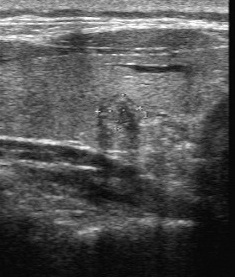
Grey-scale thyroid ultrasound image.
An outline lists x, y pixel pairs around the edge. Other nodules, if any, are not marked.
{"nodules": [{"outline": [98, 96, 93, 106, 93, 131, 102, 141, 120, 150, 137, 150, 144, 136, 145, 109, 136, 100, 114, 91]}], "biopsy": "benign"}